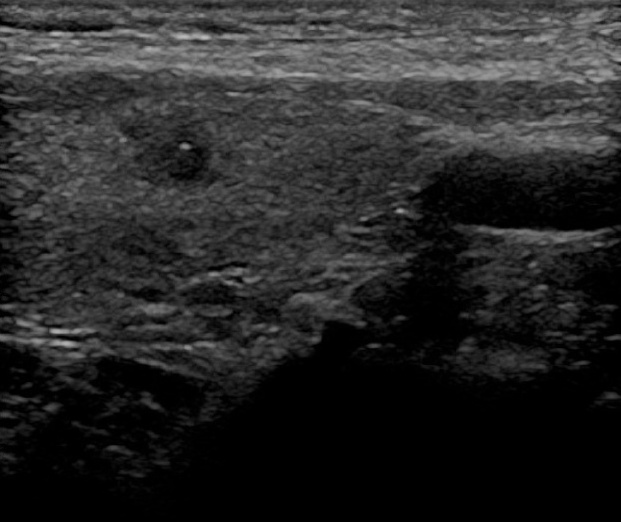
Grey-scale thyroid ultrasound image.
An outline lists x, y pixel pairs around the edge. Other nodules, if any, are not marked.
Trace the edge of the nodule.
[115, 122, 115, 131, 130, 154, 127, 174, 136, 180, 168, 191, 191, 190, 210, 180, 212, 142, 205, 124, 195, 111, 178, 108, 142, 112]
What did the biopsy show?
Malignant.